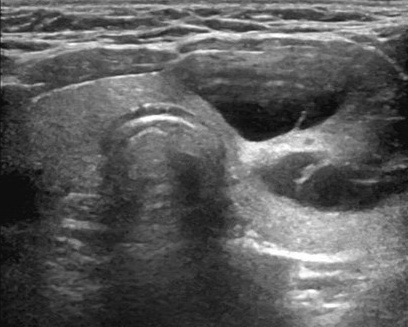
B-mode thyroid ultrasound.
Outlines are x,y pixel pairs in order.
A focal thyroid nodule is seen at [155,73,179,82,182,91,215,110,231,130,241,164,274,197,342,218,408,204,408,73,384,49,329,39,320,45,269,45,259,54,201,51]. Benign on needle biopsy.